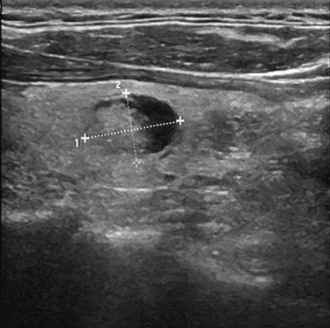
Neck ultrasound showing the thyroid, grey scale.
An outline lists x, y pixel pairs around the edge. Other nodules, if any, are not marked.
{"nodules": [{"outline": [83, 116, 81, 128, 83, 146, 103, 159, 116, 162, 151, 164, 174, 154, 184, 136, 181, 116, 175, 103, 166, 97, 131, 90, 104, 92, 90, 102]}], "biopsy": "benign"}